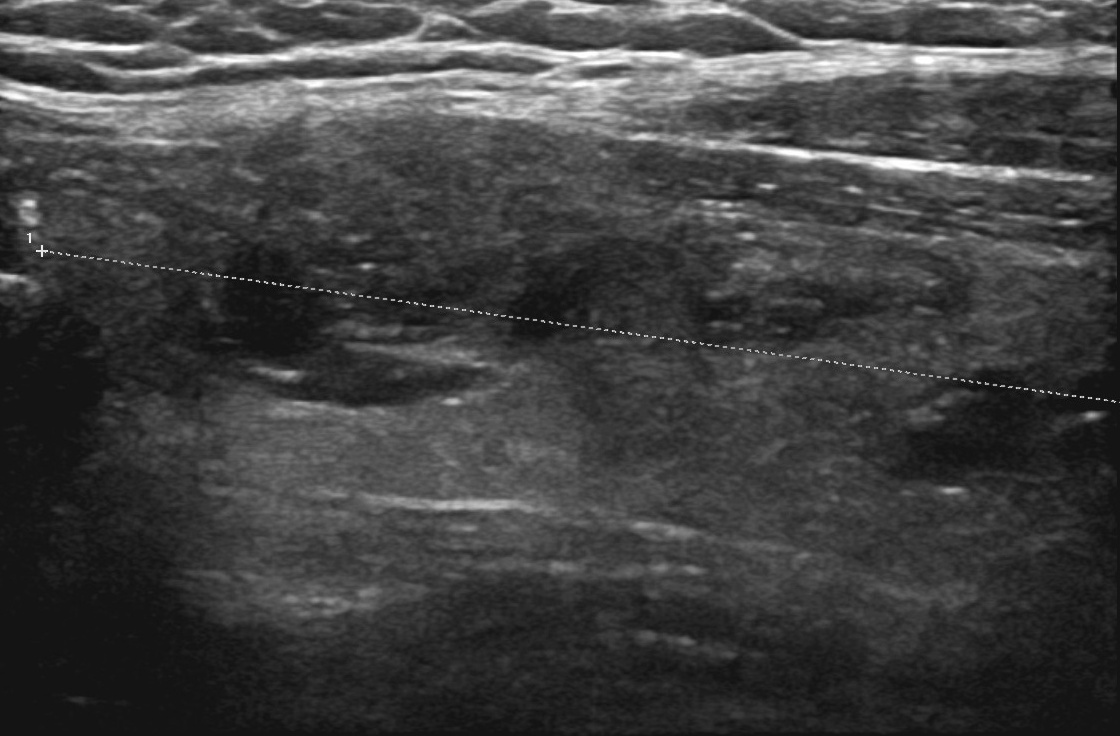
Thyroid sonogram, B-mode.
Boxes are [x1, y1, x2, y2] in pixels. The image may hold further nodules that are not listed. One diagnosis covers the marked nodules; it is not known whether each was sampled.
Finding: There are two marked nodules (left to right): [155, 189, 606, 412]; [659, 225, 973, 359].
Diagnosis on record: benign, recorded for the image as a whole.